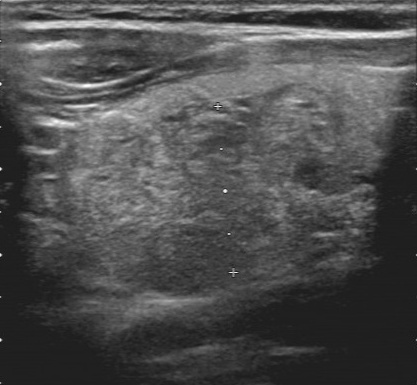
B-mode ultrasound of the thyroid.
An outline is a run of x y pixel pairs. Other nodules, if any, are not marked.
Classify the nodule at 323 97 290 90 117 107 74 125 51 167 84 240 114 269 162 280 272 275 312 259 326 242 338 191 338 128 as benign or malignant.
Needle biopsy: benign.